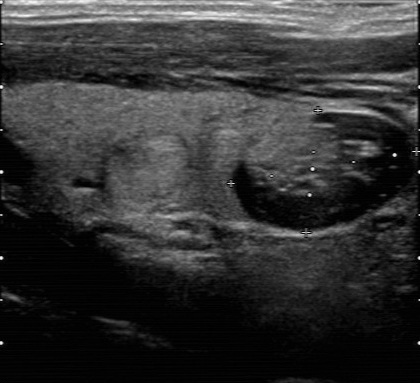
Thyroid sonogram, B-mode.
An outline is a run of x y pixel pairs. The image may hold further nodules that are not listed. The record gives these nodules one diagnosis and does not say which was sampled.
Two nodules are marked, from left to right: 181 133 161 130 113 142 100 187 114 204 141 214 163 211 182 198 184 177 190 156; 408 132 347 115 268 122 231 159 226 189 248 219 339 226 391 198 412 167. One diagnosis is recorded for this image: benign.